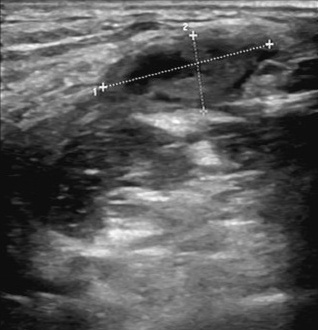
Neck ultrasound showing the thyroid, grey scale.
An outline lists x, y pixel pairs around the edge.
nodule: [295, 59, 283, 37, 267, 24, 220, 24, 192, 33, 158, 33, 122, 46, 98, 73, 91, 93, 93, 100, 146, 116, 179, 111, 210, 114, 234, 104, 253, 82, 285, 72]
biopsy: malignant